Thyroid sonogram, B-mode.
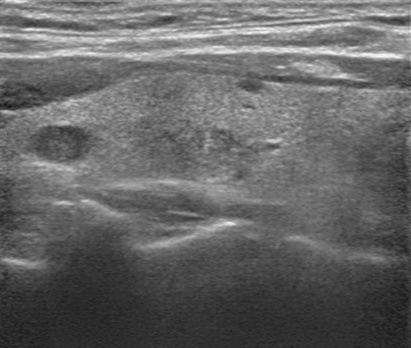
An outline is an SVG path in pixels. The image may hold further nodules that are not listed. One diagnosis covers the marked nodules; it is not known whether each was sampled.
Nodule 1: M22 149L23 151L52 164H79L95 154V138L86 128L50 122L30 134Z
Nodule 2: M160 138L170 151L172 176L234 188L247 186L265 174L282 154L286 137L257 126L241 133L202 120L189 119L165 131Z
Recorded diagnosis: benign (for the image as a whole)